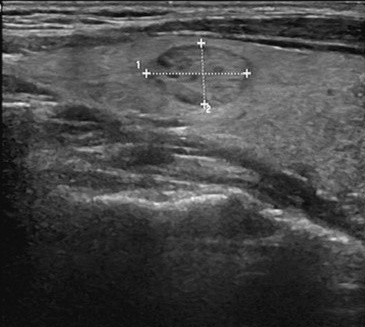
Thyroid sonogram, B-mode.
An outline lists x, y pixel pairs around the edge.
A nodule is marked at [260, 67, 250, 59, 211, 43, 174, 44, 143, 64, 143, 77, 150, 89, 192, 109, 209, 109, 229, 106, 237, 102, 248, 92]. Its width is about a third of the image's. Benign on needle biopsy.